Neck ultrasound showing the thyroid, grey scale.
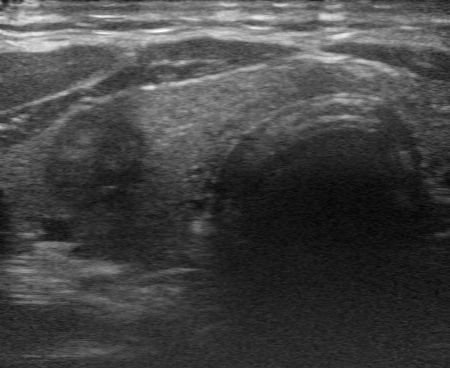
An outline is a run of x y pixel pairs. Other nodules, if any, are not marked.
Finding: A nodule is marked at 33 153 25 169 33 194 22 219 42 233 27 240 65 242 47 249 73 261 141 272 205 267 186 224 208 208 217 148 194 159 186 172 174 172 149 139 142 98 130 93 69 115.
Biopsy outcome: malignant.